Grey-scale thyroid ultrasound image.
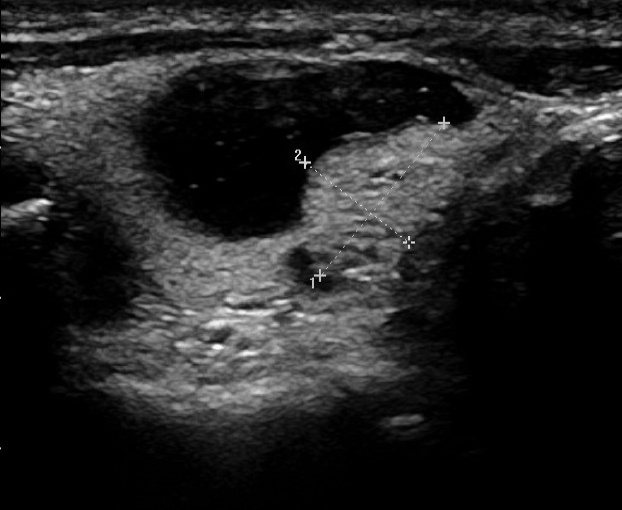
The image carries calipers.
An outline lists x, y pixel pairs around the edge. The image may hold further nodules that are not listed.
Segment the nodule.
[104, 102, 123, 168, 166, 226, 329, 307, 367, 300, 487, 190, 527, 127, 519, 89, 465, 62, 402, 48, 218, 47, 117, 83]
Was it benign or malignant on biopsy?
Benign on needle biopsy.